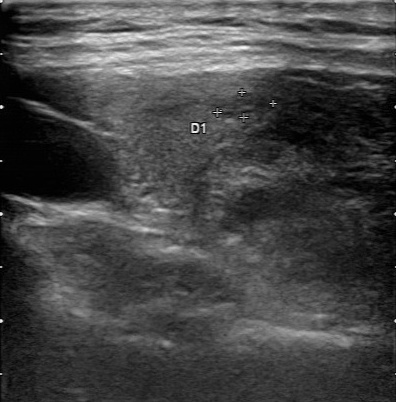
Neck ultrasound showing the thyroid, grey scale.
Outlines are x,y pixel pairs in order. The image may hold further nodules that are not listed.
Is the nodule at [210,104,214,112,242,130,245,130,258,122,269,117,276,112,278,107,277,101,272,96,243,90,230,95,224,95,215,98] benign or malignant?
Benign.